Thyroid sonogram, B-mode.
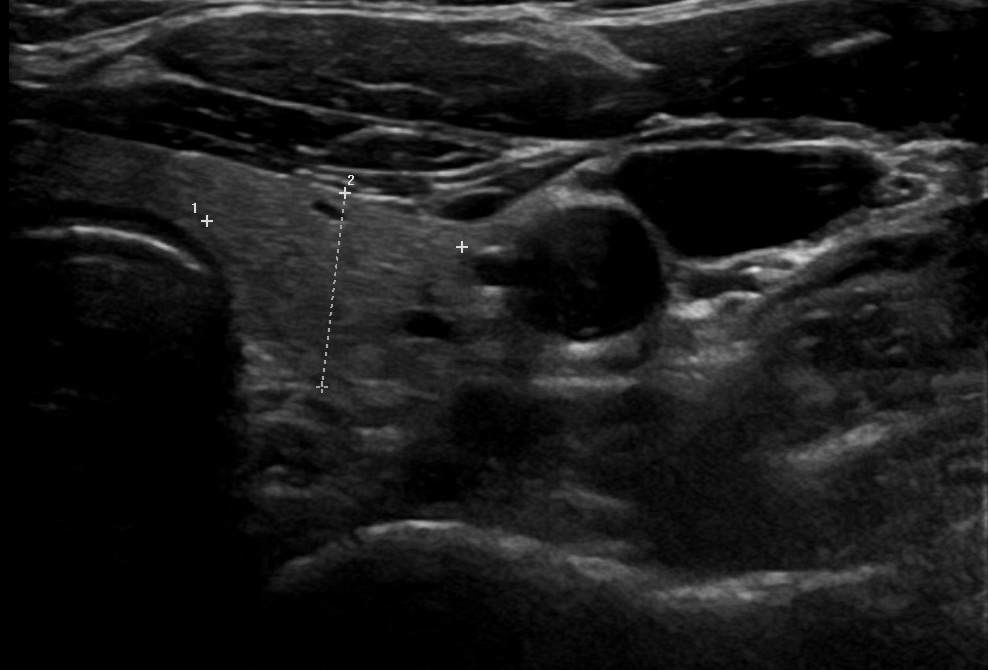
The image carries calipers.
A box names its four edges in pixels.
Findings: Thyroid nodule: left=378, top=281, right=477, bottom=346.
Recorded diagnosis: benign.